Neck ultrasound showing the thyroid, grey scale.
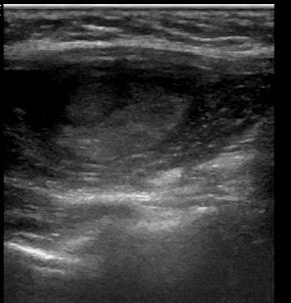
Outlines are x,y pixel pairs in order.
Benign nodule (needle biopsy): [16,75,19,144,45,166,136,171,210,154,239,128,242,88,234,67,220,61,167,53,40,53,25,58].